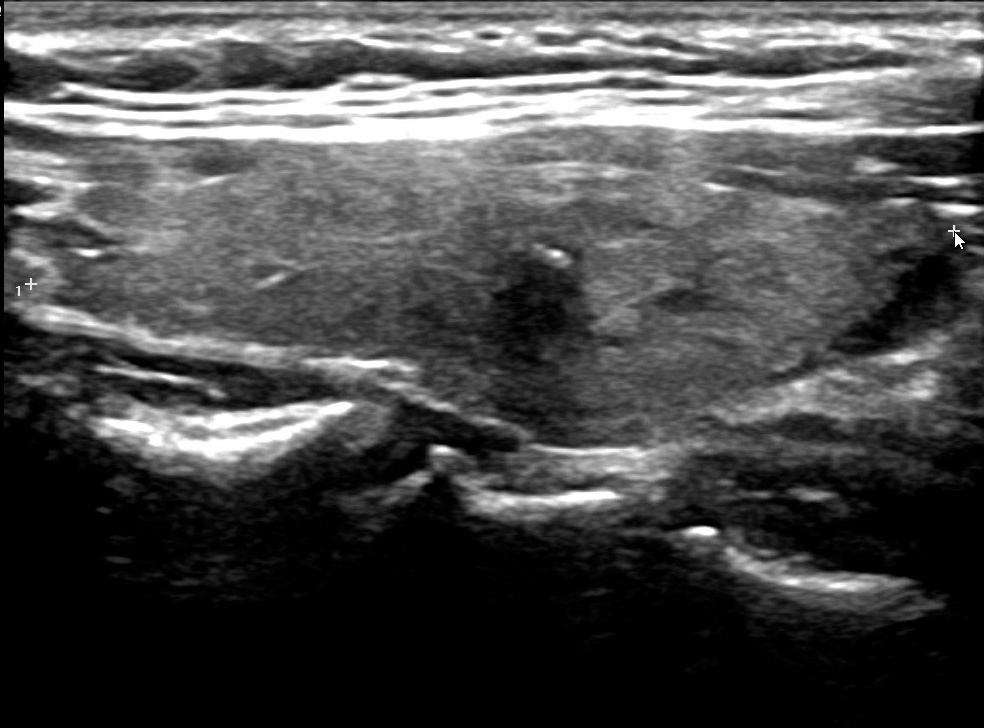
Neck ultrasound showing the thyroid, grey scale.
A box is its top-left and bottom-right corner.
A focal thyroid nodule is seen at (482, 228), (593, 373). Benign on needle biopsy.